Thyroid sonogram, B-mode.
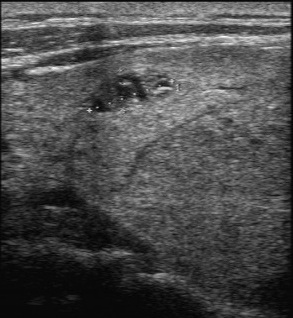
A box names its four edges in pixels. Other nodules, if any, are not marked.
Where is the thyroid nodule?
left=86, top=73, right=174, bottom=110
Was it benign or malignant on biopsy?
Benign.